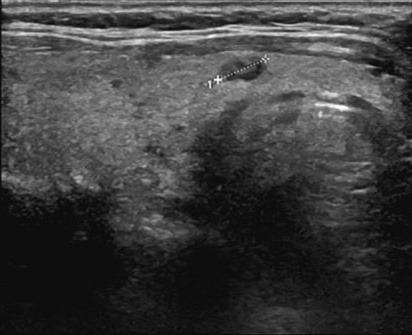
Thyroid sonogram, B-mode.
The image carries calipers.
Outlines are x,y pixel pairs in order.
A focal thyroid nodule is seen at [267,56,260,53,239,53,225,59,219,65,218,74,224,84,239,80,246,82,259,80,267,71,269,64]. Recorded diagnosis: benign.